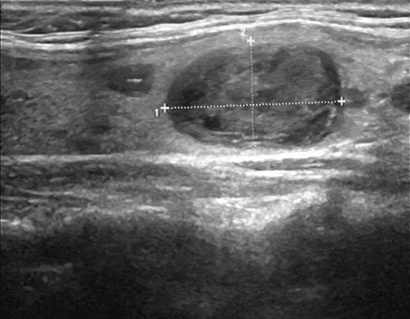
B-mode thyroid ultrasound.
Calipers have been placed.
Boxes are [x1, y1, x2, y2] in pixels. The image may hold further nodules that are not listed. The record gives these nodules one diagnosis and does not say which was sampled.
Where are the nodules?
Two nodules are marked, from left to right: [110, 64, 152, 97]; [166, 42, 343, 150].
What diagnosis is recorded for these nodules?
The diagnosis recorded for this image is benign.